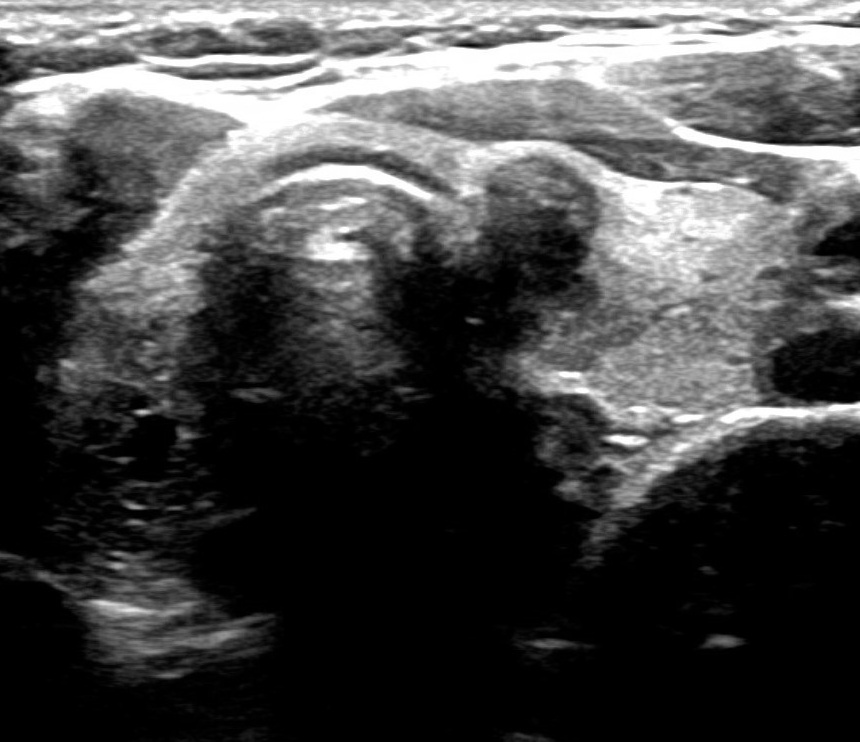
B-mode thyroid ultrasound.
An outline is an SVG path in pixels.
Thyroid nodule: M530 150L512 157L484 177L485 216L479 219L476 241L487 263L513 296L571 297L593 280L584 269L606 213L601 191L584 169L557 156Z. Its width is about a sixth of the image's. Cytology from needle biopsy was malignant.